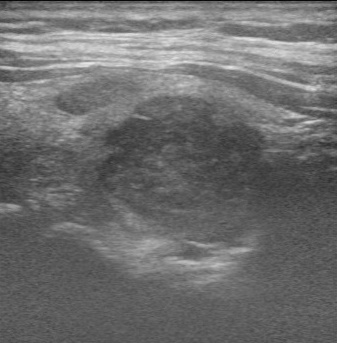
Thyroid sonogram, B-mode.
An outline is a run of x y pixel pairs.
Finding: A nodule is marked at 119 115 104 132 81 175 81 203 97 220 125 234 214 242 240 229 254 211 266 178 260 135 245 118 210 98 173 92 144 98.
Biopsy outcome: benign.